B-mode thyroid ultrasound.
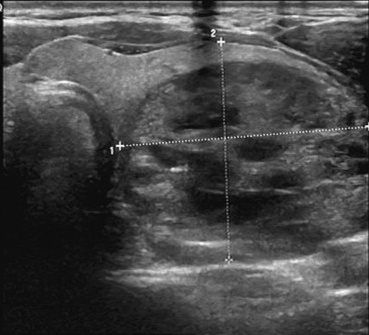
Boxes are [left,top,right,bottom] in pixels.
Location: [124,61,366,266]
Cytology: benign